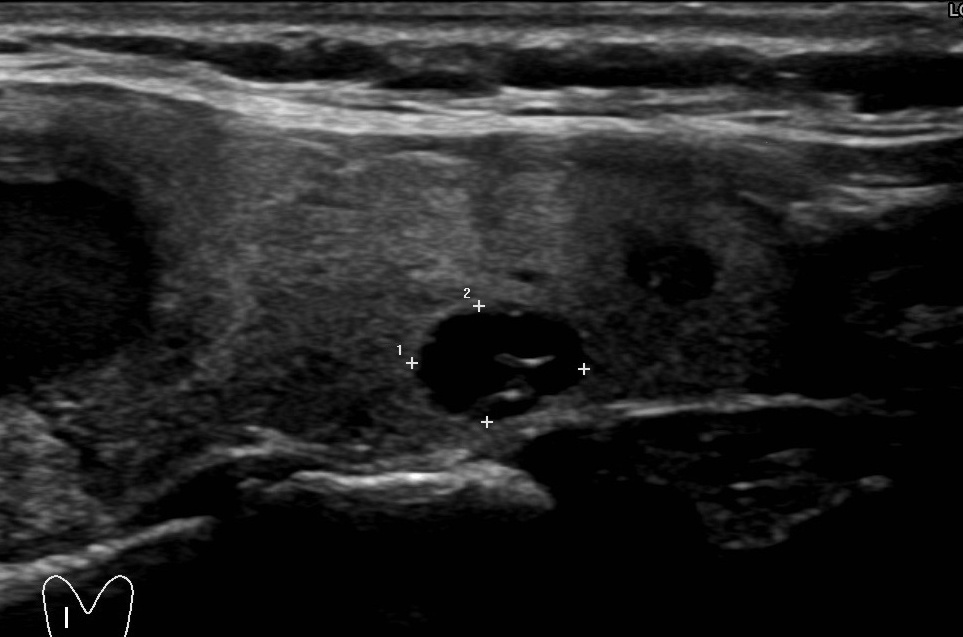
Thyroid sonogram, B-mode.
The image carries calipers.
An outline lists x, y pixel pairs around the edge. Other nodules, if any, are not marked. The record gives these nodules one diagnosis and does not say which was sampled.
Finding: There are two marked nodules (left to right): [569, 317, 500, 298, 438, 316, 425, 328, 408, 373, 425, 406, 495, 428, 564, 400, 581, 384, 589, 349, 585, 331]; [614, 216, 609, 228, 617, 243, 617, 266, 621, 280, 633, 295, 699, 313, 720, 294, 720, 264, 694, 227, 672, 226, 655, 235, 632, 221].
Diagnosis on record: benign, recorded for the image as a whole.